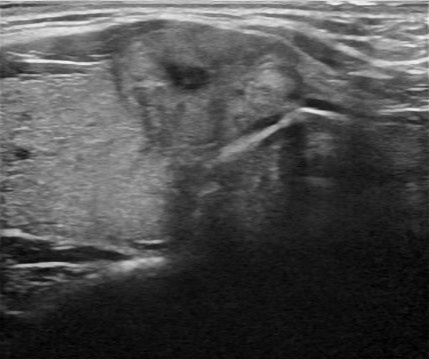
B-mode thyroid ultrasound.
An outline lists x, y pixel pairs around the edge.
Location: [112, 78, 124, 107, 149, 133, 136, 152, 169, 162, 167, 171, 213, 165, 231, 144, 291, 111, 309, 87, 289, 54, 207, 64, 199, 58, 190, 34, 163, 29, 130, 39]
Cytology: malignant